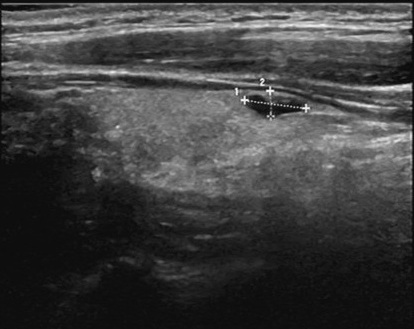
Neck ultrasound showing the thyroid, grey scale.
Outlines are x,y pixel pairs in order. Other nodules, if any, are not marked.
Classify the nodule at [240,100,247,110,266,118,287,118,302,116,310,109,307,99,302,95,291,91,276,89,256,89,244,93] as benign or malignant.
Biopsy result: benign.